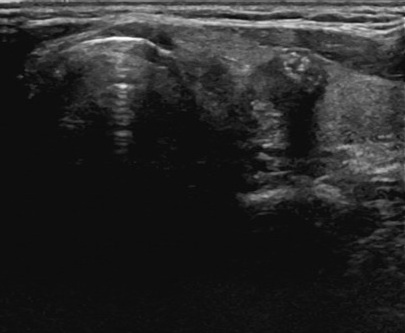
B-mode thyroid ultrasound.
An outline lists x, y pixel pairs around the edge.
A thyroid nodule, malignant on biopsy, at [248, 71, 246, 84, 248, 92, 252, 96, 260, 100, 289, 103, 310, 99, 323, 87, 326, 79, 326, 68, 321, 60, 305, 51, 296, 49, 277, 50, 267, 59, 252, 65].